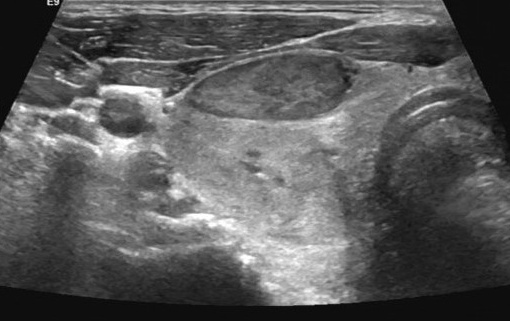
Still image from a thyroid ultrasound examination.
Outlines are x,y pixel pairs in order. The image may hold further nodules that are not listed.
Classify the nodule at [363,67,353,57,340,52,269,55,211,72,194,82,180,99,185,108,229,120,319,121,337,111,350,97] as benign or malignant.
Needle biopsy: benign.